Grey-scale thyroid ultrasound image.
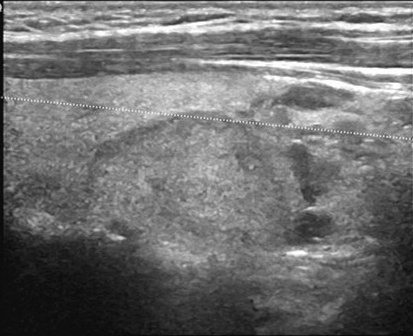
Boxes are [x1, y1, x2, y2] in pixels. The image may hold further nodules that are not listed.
{"nodules": [{"box": [85, 81, 413, 271]}], "biopsy": "benign"}